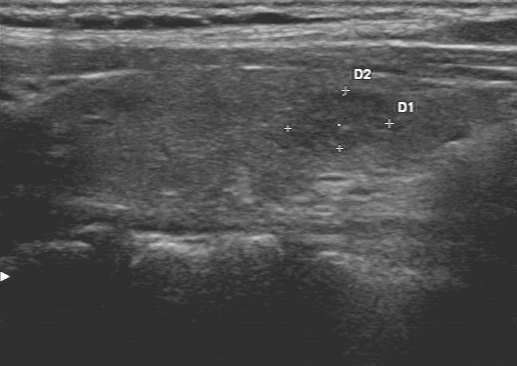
B-mode ultrasound of the thyroid.
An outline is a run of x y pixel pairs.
A focal thyroid nodule is seen at 260 130 263 140 297 154 304 151 320 160 385 147 416 165 445 144 474 134 470 122 426 94 332 87 301 98 290 108 283 125. Needle biopsy: benign.